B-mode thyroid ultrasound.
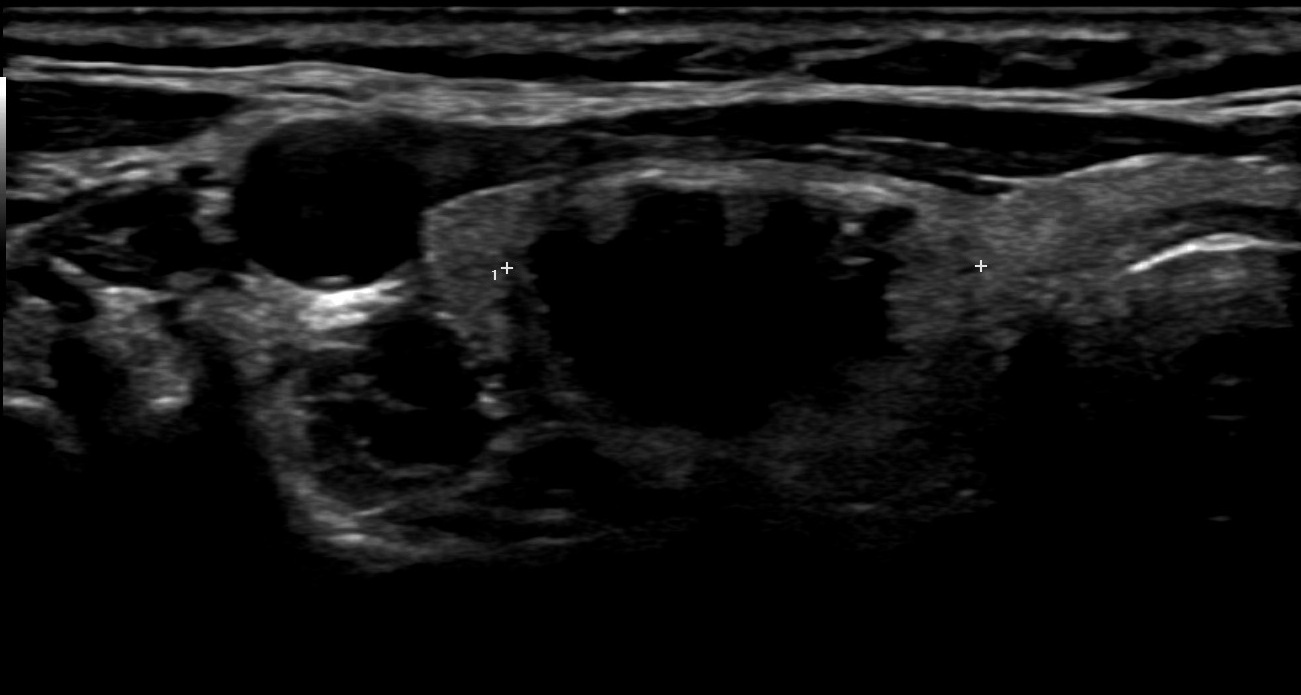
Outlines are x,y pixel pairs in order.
There is a thyroid nodule at [504,249,493,304,507,397,576,438,681,456,815,455,908,416,981,276,981,246,961,223,884,187,631,182,547,208]. Its width is about two fifths of the image's. It was benign on biopsy.